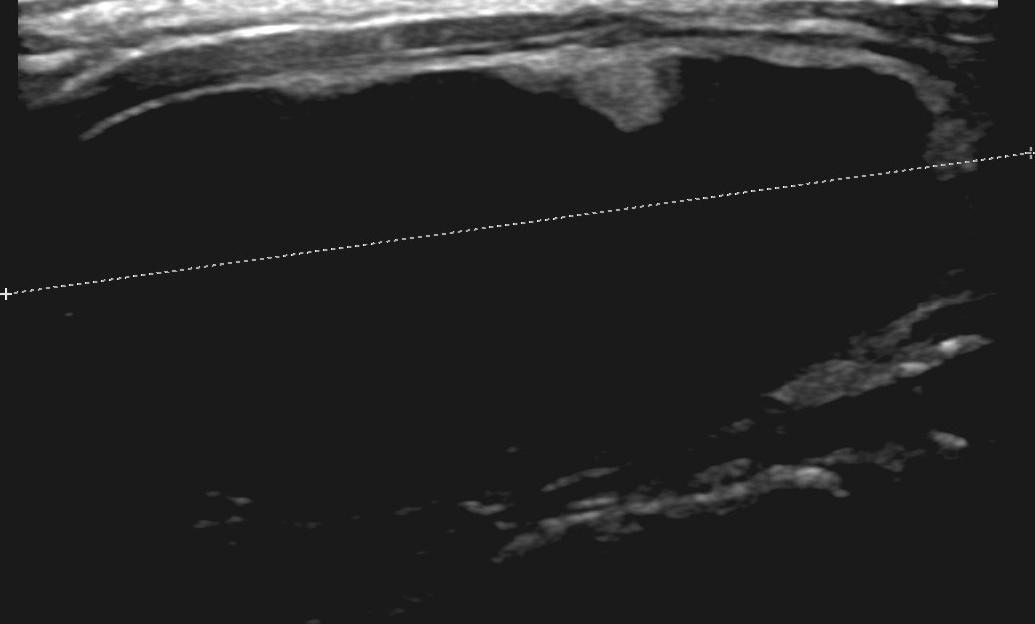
Still image from a thyroid ultrasound examination.
The image carries calipers.
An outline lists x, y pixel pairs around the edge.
Thyroid nodule: [1020, 158, 998, 98, 909, 36, 582, 32, 107, 80, 21, 151, 0, 419, 57, 506, 245, 555, 440, 555, 919, 471, 989, 404]. Biopsy result: benign.